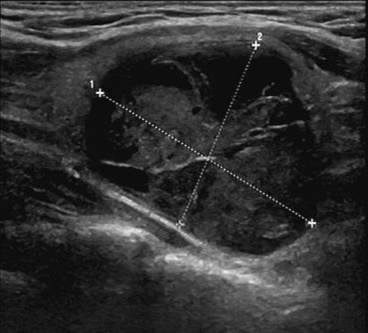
Still image from a thyroid ultrasound examination.
Calipers are visible.
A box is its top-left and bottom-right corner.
Thyroid nodule: (69, 30), (322, 253). Benign on needle biopsy.